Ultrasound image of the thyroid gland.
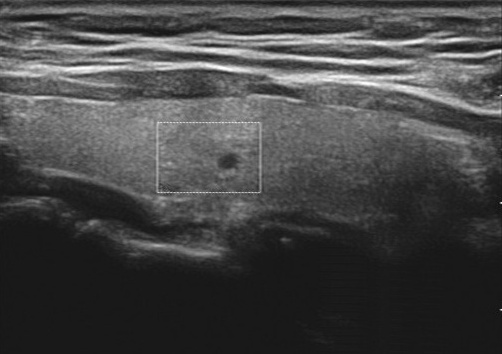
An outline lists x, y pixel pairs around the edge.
A focal thyroid nodule is seen at [235, 152, 224, 152, 217, 159, 217, 168, 226, 173, 236, 169, 241, 159]. Recorded diagnosis: benign.